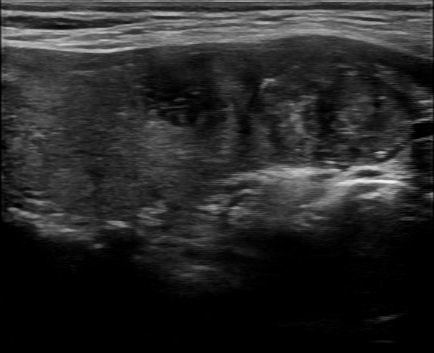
B-mode thyroid ultrasound.
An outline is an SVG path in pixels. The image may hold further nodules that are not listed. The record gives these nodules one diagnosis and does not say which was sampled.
Two nodules are marked, from left to right: M139 83L136 93L138 107L144 114L166 125L213 134L221 129L227 119L230 110V97L226 89L205 72L169 67L154 71Z; M246 97L244 110L257 135L283 156L309 165L384 162L407 146L416 123V106L410 95L373 72L339 58L289 62L264 76Z. The diagnosis recorded for this image is malignant.